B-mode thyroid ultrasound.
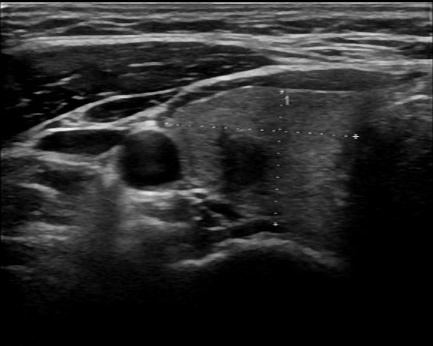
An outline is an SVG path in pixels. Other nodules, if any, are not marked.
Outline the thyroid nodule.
M219 123L217 130L209 134L207 144L213 151L214 169L220 181L216 188V193L224 197L237 194H259L274 198L272 152L268 143L256 136L245 134L236 128Z
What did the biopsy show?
Needle biopsy: malignant.